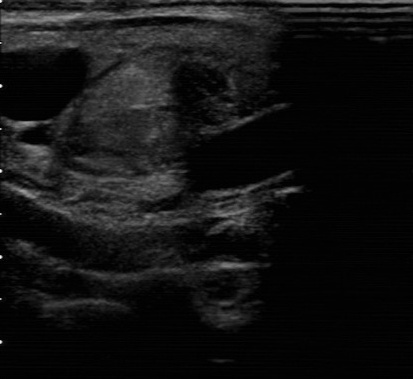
B-mode ultrasound of the thyroid.
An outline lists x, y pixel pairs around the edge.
Findings: A nodule is marked at [278, 46, 258, 26, 224, 16, 49, 20, 15, 30, 0, 63, 0, 136, 8, 173, 24, 195, 46, 206, 113, 222, 199, 207, 267, 183, 288, 170, 302, 122, 301, 100].
Cytology: benign.